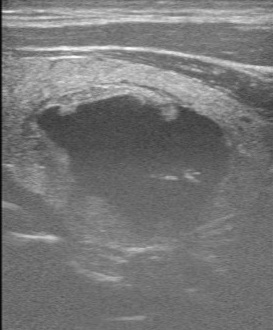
Still image from a thyroid ultrasound examination.
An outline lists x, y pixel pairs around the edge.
Nodule: [30, 111, 26, 131, 34, 160, 61, 202, 97, 227, 148, 234, 190, 228, 209, 214, 227, 171, 228, 140, 220, 125, 184, 101, 142, 85, 93, 84, 60, 91]
Biopsy result: benign